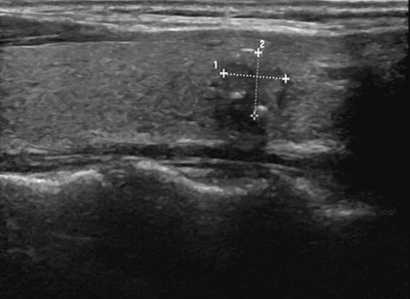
B-mode ultrasound of the thyroid.
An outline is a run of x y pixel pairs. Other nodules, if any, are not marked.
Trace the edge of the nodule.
240 49 220 66 215 75 214 86 220 98 232 109 256 117 280 109 288 101 290 81 287 74 273 58 264 52 254 48
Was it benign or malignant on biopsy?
Benign.